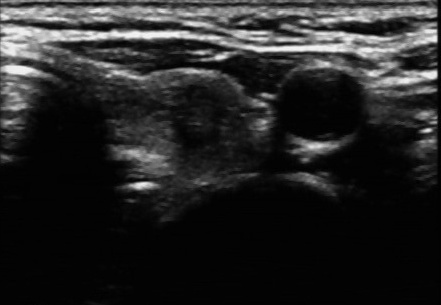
B-mode ultrasound of the thyroid.
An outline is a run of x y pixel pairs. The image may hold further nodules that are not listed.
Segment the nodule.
181 86 174 92 170 102 171 123 179 148 193 152 221 144 224 120 230 108 229 99 217 90 195 83 187 83
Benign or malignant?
Malignant.